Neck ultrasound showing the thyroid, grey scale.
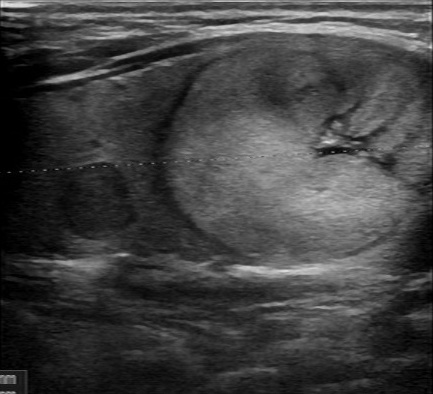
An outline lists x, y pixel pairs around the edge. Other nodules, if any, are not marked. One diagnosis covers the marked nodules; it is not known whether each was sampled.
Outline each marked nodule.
Two nodules are marked, from left to right: [108, 164, 84, 165, 72, 171, 63, 183, 62, 209, 65, 221, 75, 234, 83, 238, 99, 238, 109, 235, 124, 226, 130, 215, 127, 186, 121, 174]; [403, 58, 375, 44, 255, 46, 199, 70, 148, 137, 146, 167, 160, 201, 191, 234, 259, 264, 330, 262, 384, 243, 420, 204, 433, 167, 432, 105].
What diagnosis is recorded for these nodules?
The diagnosis recorded for this image is malignant.